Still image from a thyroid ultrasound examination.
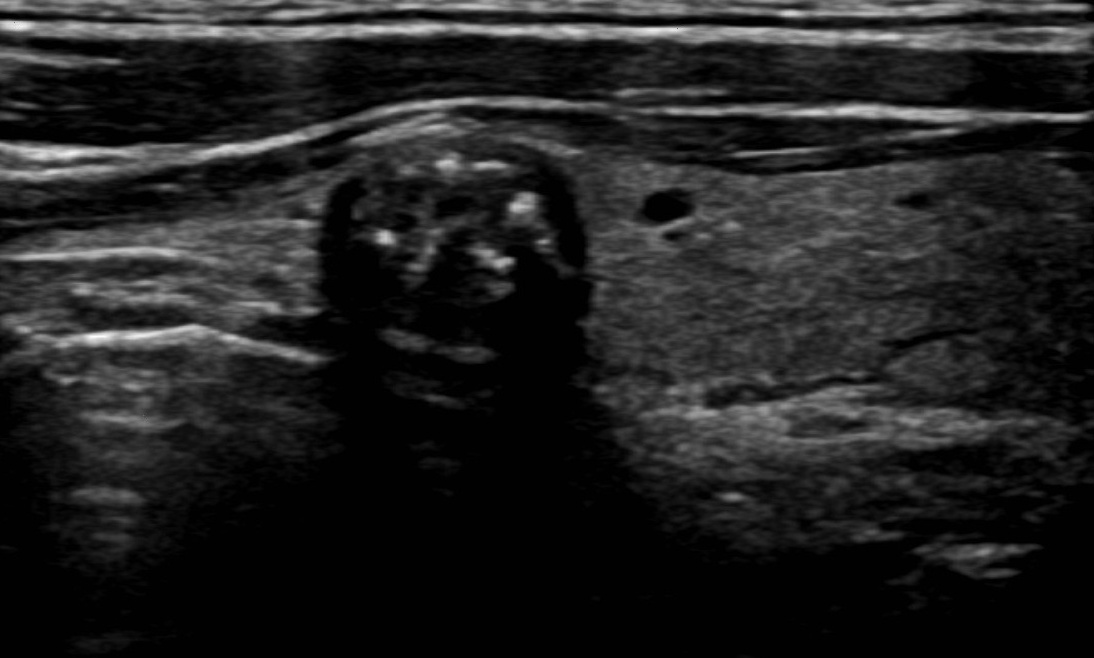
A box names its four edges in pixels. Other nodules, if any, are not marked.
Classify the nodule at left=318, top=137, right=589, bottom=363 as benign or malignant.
Needle biopsy: malignant.